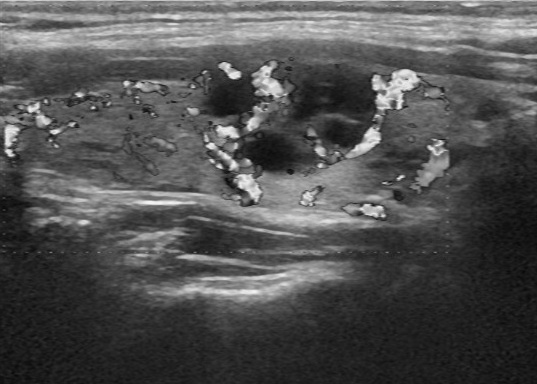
Ultrasound image of the thyroid gland.
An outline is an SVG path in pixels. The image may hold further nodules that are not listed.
Nodule: M205 101L213 115L236 119L243 156L259 169L311 172L331 164L373 128L380 88L365 70L350 63L316 56L263 55L240 63L216 82Z
Biopsy result: benign